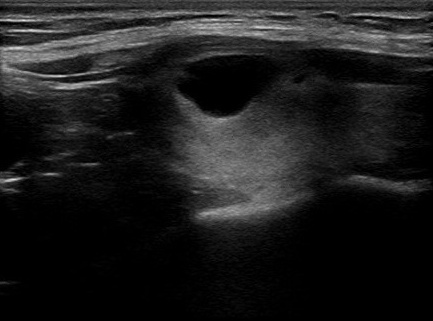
Neck ultrasound showing the thyroid, grey scale.
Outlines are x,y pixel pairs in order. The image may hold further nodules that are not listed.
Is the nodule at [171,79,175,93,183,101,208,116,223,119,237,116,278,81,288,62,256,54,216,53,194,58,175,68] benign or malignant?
Benign.